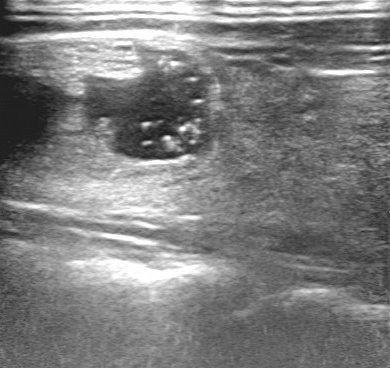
B-mode ultrasound of the thyroid.
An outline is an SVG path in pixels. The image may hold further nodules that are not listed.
Location: M93 71L86 99L106 140L117 150L133 156H174L195 152L209 141L211 86L198 66L185 56L145 50L130 51Z
Cytology: benign